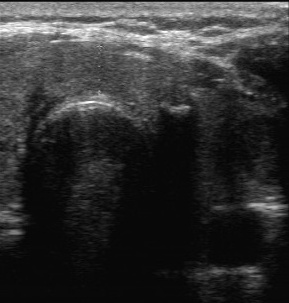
Neck ultrasound showing the thyroid, grey scale.
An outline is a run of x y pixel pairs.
Nodule: 157 100 159 108 163 109 167 114 180 117 189 116 191 105 188 102 174 101 164 96
Recorded diagnosis: malignant